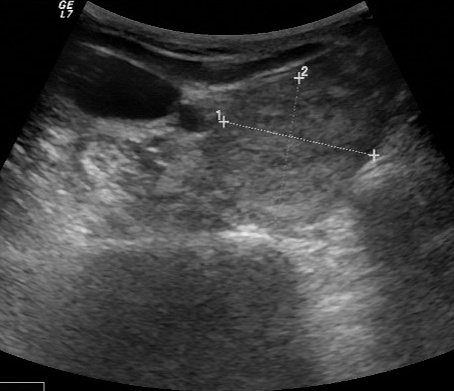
Neck ultrasound showing the thyroid, grey scale.
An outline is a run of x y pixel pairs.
Finding: Thyroid nodule: 310 74 288 74 252 88 219 118 206 141 206 160 226 197 265 226 296 228 319 222 343 202 365 164 383 152 385 126 372 107 355 91.
Biopsy outcome: benign.